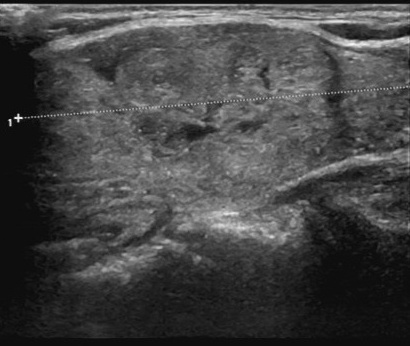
Neck ultrasound showing the thyroid, grey scale.
Calipers have been placed.
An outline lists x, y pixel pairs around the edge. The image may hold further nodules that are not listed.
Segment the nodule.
[27, 122, 44, 185, 59, 202, 90, 215, 133, 212, 263, 180, 338, 153, 349, 137, 347, 80, 333, 48, 319, 39, 153, 33, 114, 40, 47, 72]
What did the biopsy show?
Biopsy result: benign.